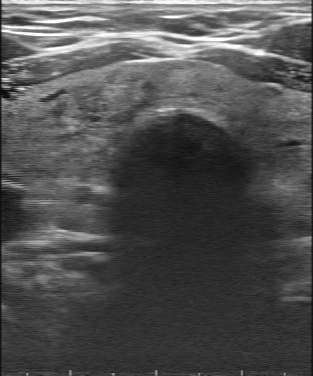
Grey-scale thyroid ultrasound image.
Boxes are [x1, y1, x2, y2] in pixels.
There is a thyroid nodule at [7, 65, 162, 189]. Needle biopsy: malignant.